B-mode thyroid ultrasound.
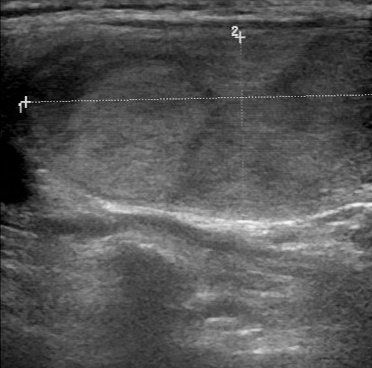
Calipers are visible.
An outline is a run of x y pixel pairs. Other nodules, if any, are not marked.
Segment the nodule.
180 57 107 60 99 74 79 84 66 100 52 154 67 178 97 193 156 197 176 187 205 134 202 87
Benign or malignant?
Needle biopsy: benign.